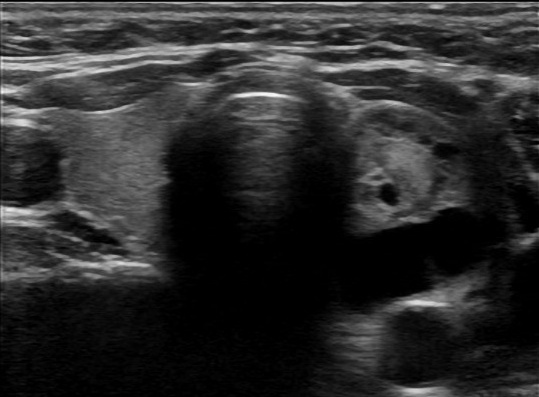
B-mode ultrasound of the thyroid.
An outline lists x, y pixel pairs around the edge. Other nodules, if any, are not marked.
{"nodules": [{"outline": [376, 105, 364, 111, 351, 126, 354, 189, 363, 208, 380, 216, 399, 219, 436, 204, 458, 165, 461, 143, 444, 125, 422, 111, 395, 105]}], "biopsy": "benign"}